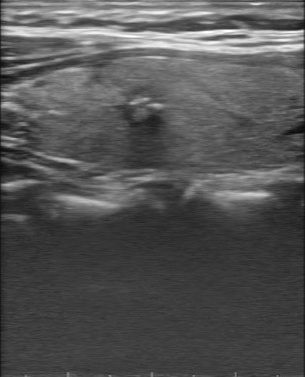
Grey-scale thyroid ultrasound image.
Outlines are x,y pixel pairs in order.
Thyroid nodule: [171,103,167,94,158,86,152,83,148,85,133,84,118,87,105,109,116,116,121,124,126,127,140,131,156,131,168,123]. It spans about a fifth of the image width. Biopsy result: malignant.